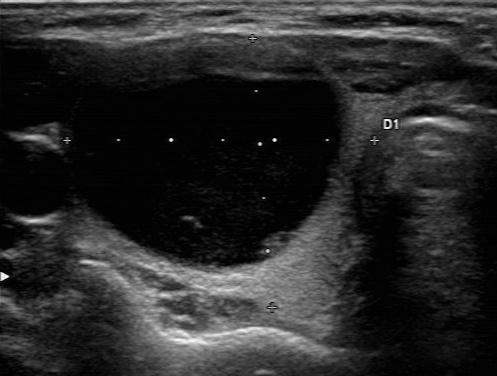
B-mode thyroid ultrasound.
Calipers are visible.
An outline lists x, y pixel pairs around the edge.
Location: [328, 76, 285, 63, 164, 64, 93, 75, 77, 83, 55, 122, 62, 163, 109, 230, 186, 272, 259, 260, 316, 222, 339, 181, 341, 146]
Cytology: benign